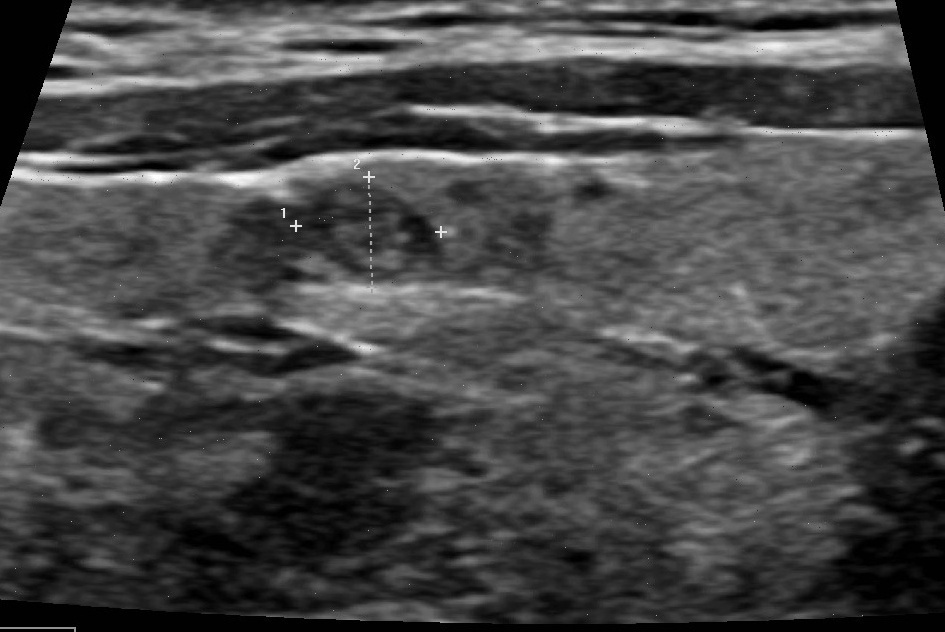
Thyroid sonogram, B-mode.
Calipers have been placed.
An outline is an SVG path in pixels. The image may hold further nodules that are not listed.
Nodule: M615 197L581 159L531 172L499 160L455 176L294 172L282 179L288 195L229 205L195 233V286L229 304L337 286L536 298L574 274L554 233L558 222Z
Biopsy result: malignant